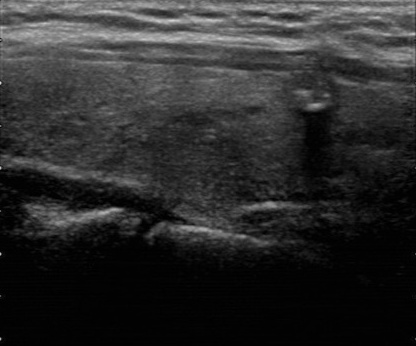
Still image from a thyroid ultrasound examination.
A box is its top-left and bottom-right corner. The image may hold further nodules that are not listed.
Findings: A focal thyroid nodule is seen at (276, 73), (337, 112).
Cytology: malignant.